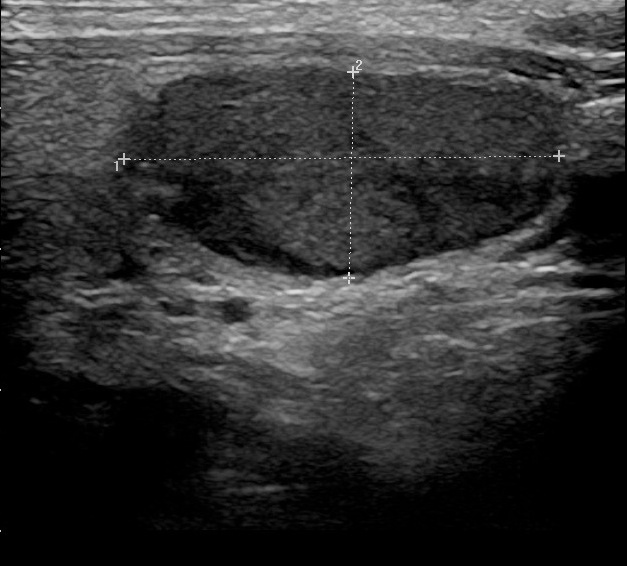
B-mode thyroid ultrasound.
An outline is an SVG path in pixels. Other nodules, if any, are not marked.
Finding: Thyroid nodule: M122 134L134 189L164 228L238 264L286 273L381 271L510 241L543 221L572 168L570 116L556 97L517 70L482 65L193 70L138 94Z.
Biopsy outcome: benign.